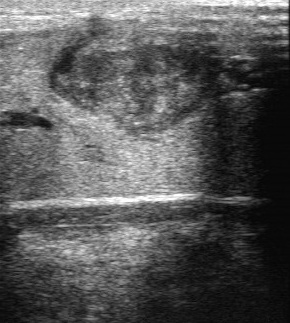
Grey-scale thyroid ultrasound image.
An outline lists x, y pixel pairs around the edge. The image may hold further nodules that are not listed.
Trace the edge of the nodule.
[44, 89, 67, 105, 137, 136, 185, 122, 199, 114, 212, 98, 209, 65, 202, 50, 151, 36, 83, 36, 61, 52]
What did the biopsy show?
Malignant.